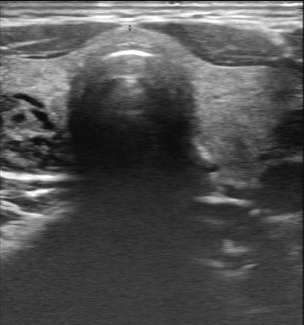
Still image from a thyroid ultrasound examination.
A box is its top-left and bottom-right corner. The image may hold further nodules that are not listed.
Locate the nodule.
(0, 91), (63, 176)
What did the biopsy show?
Biopsy result: malignant.